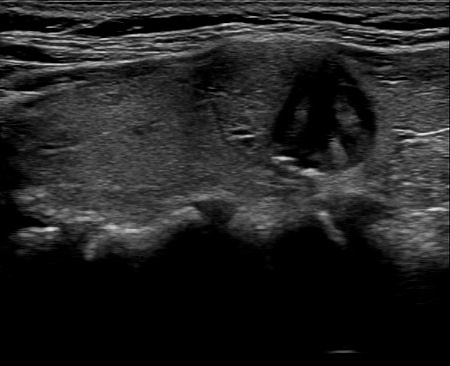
Still image from a thyroid ultrasound examination.
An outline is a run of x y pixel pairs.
A focal thyroid nodule is seen at 191 69 188 90 208 135 281 171 308 179 346 173 363 163 379 142 381 121 373 92 359 70 337 54 294 45 245 45 215 50. Biopsy result: benign.